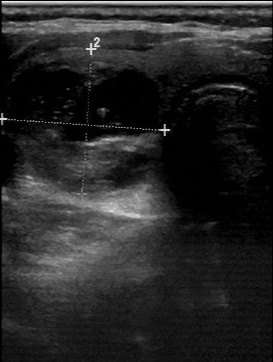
Neck ultrasound showing the thyroid, grey scale.
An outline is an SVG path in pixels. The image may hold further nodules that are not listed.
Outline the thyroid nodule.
M23 63L9 85L5 128L46 182L76 201L119 198L149 182L163 154L167 120L162 89L151 77L126 63L90 55L52 56Z
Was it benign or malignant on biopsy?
Biopsy result: malignant.